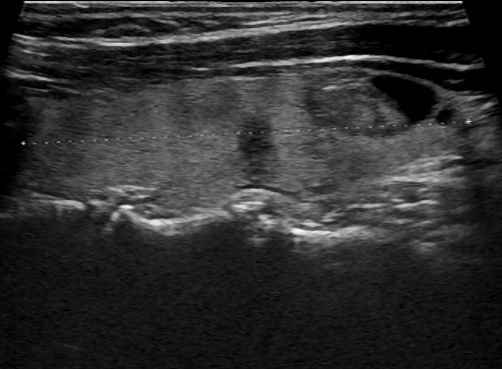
B-mode ultrasound of the thyroid.
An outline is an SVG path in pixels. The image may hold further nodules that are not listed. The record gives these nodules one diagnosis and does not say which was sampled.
Two nodules are marked, from left to right: M253 116L248 117L242 123L239 130V143L242 150L248 156L258 157L270 151L273 145L274 137L270 122L265 117Z; M300 90V103L310 120L321 129L338 136L377 140L404 133L421 123L448 124L453 120L451 106L437 90L413 76L391 70H326L305 79Z. One diagnosis is recorded for this image: malignant.